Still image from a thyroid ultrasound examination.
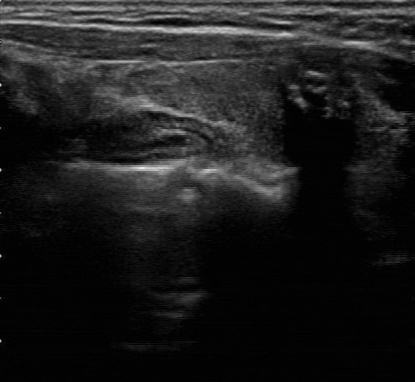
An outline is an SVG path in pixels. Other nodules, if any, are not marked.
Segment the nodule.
M363 99L356 77V68L346 50L339 45L280 46L269 52L260 74L265 90L281 92L294 110L319 120L351 118L359 109Z
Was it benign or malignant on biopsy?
Malignant.